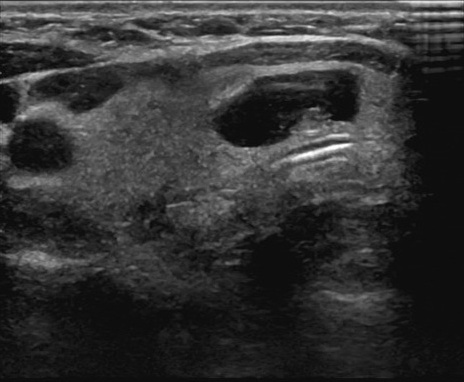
B-mode ultrasound of the thyroid.
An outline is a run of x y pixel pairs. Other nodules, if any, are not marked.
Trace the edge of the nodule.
363 88 353 73 336 68 266 76 221 100 212 111 214 128 222 141 243 149 273 143 299 126 312 122 339 126 353 119
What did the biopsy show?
Cytology from needle biopsy was benign.